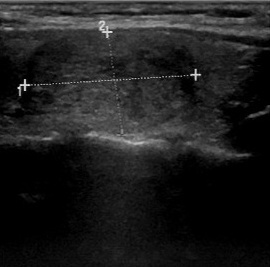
Neck ultrasound showing the thyroid, grey scale.
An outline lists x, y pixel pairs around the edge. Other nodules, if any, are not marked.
{"nodules": [{"outline": [24, 66, 25, 86, 49, 120, 86, 136, 145, 134, 181, 118, 197, 97, 197, 69, 137, 35, 91, 32, 56, 38, 33, 48]}], "biopsy": "benign"}